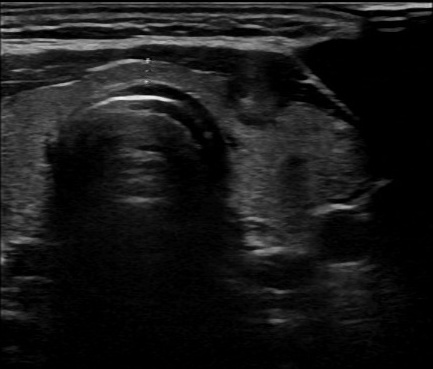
Neck ultrasound showing the thyroid, grey scale.
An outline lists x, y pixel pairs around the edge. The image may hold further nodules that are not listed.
{"nodules": [{"outline": [224, 78, 223, 93, 227, 108, 233, 117, 245, 126, 260, 129, 273, 126, 281, 122, 292, 107, 291, 99, 257, 87, 239, 79, 230, 77]}], "biopsy": "malignant"}